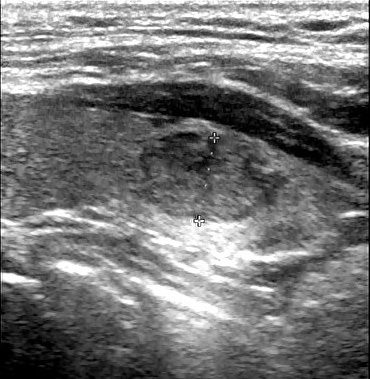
Still image from a thyroid ultrasound examination.
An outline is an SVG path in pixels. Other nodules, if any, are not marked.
A nodule is marked at M140 143L137 165L147 190L166 209L178 216L200 223H231L257 214L276 197L279 180L277 168L261 152L243 141L178 130Z. Needle biopsy: malignant.